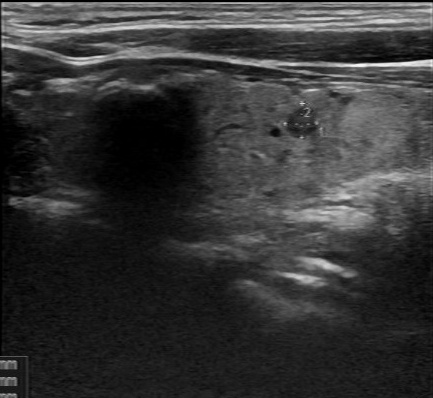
B-mode ultrasound of the thyroid.
The image carries calipers.
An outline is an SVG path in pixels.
There is a thyroid nodule at M293 104L284 111L281 117V128L283 133L297 139L311 138L324 130V118L318 108L307 103Z. Recorded diagnosis: benign.